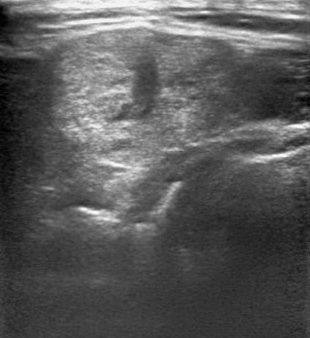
Grey-scale thyroid ultrasound image.
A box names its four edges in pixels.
Benign nodule (needle biopsy): left=47, top=28, right=248, bottom=164.